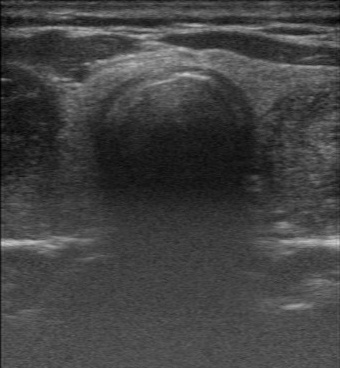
B-mode ultrasound of the thyroid.
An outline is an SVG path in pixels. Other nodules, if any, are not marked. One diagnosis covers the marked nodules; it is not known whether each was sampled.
There are two marked nodules (left to right): M0 59L1 186H12L34 176L51 160L57 145L61 114L58 96L45 76L32 68Z; M326 78L283 93L270 107L259 137V166L264 185L277 203L300 221L340 239V79Z. One diagnosis is recorded for this image: benign.